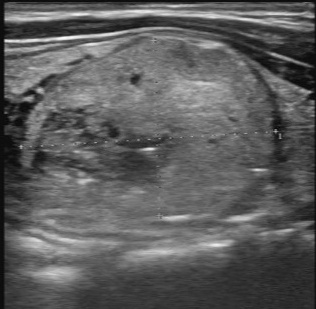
Thyroid sonogram, B-mode.
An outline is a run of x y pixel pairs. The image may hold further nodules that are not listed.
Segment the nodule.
264 84 224 49 156 38 117 45 66 74 33 105 15 145 23 195 41 213 68 219 171 224 229 212 272 161 276 118
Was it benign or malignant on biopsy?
Cytology from needle biopsy was benign.